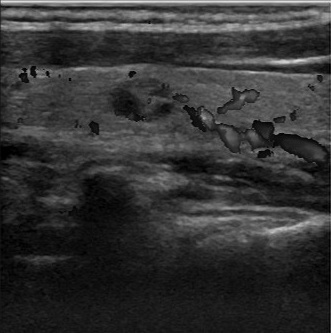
Still image from a thyroid ultrasound examination.
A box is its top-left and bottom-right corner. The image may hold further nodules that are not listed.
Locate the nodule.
(111, 77), (175, 122)
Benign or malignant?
Benign.